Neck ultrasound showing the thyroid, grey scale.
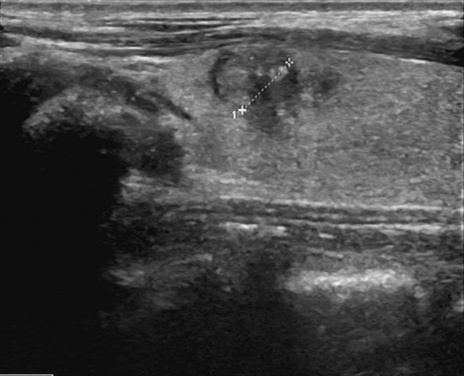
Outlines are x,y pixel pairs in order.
Ultrasound: The nodule is at [210,71,214,91,234,117,252,127,276,132,295,128,311,119,340,85,337,73,323,62,272,43,255,43,222,50,214,59].
Biopsy: malignant.